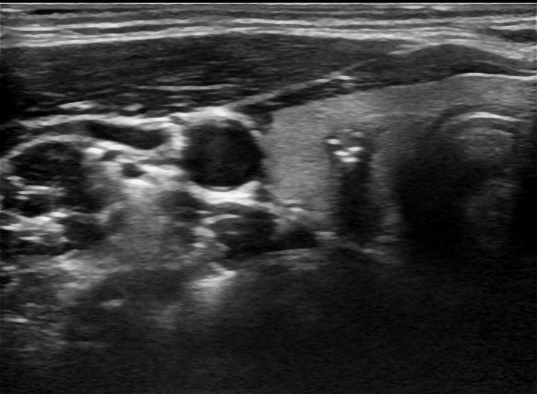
Thyroid sonogram, B-mode.
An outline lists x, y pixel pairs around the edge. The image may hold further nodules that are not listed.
{"nodules": [{"outline": [324, 133, 321, 139, 323, 152, 333, 163, 347, 170, 364, 168, 374, 161, 378, 151, 377, 137, 367, 128, 361, 125, 345, 122]}], "recorded_diagnosis": "malignant"}